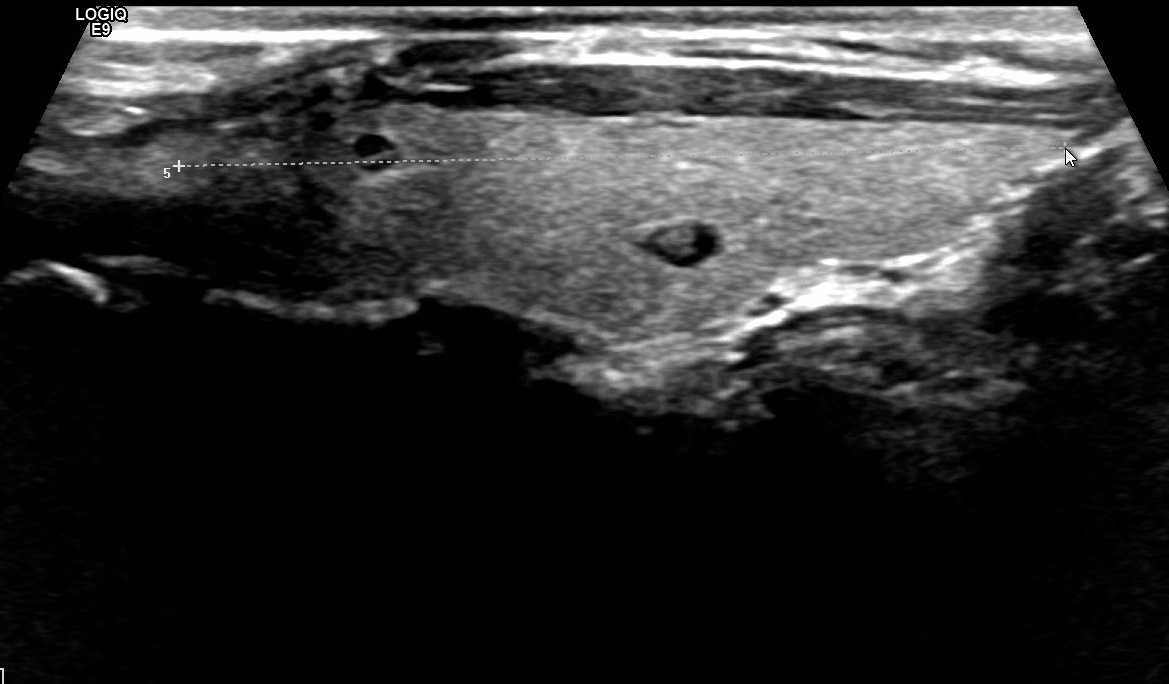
Still image from a thyroid ultrasound examination.
Calipers are visible.
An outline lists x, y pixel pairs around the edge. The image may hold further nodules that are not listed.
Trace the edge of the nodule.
[730, 241, 725, 225, 697, 214, 667, 223, 649, 232, 631, 246, 651, 253, 675, 266, 696, 266, 719, 258]
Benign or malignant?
The diagnosis on record is benign.